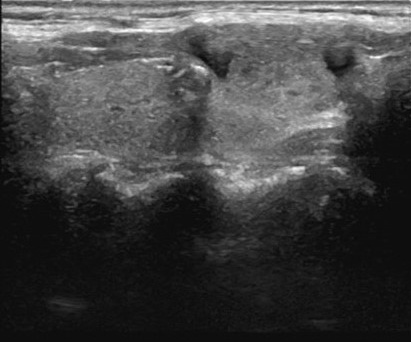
Thyroid sonogram, B-mode.
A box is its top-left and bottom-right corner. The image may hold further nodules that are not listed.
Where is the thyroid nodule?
(165, 60), (213, 112)
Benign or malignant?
Biopsy result: malignant.